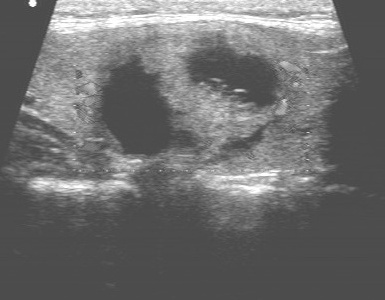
Thyroid sonogram, B-mode.
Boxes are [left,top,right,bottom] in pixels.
nodule: [96,46,279,168]
biopsy: benign